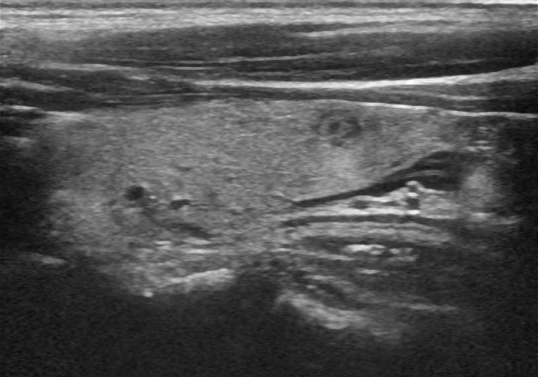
Neck ultrasound showing the thyroid, grey scale.
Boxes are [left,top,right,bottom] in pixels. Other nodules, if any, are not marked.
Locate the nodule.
[307,112,363,144]
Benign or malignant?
The diagnosis on record is benign.